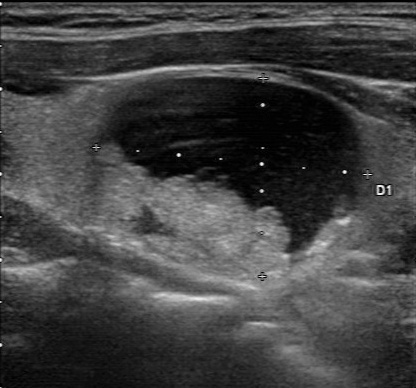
B-mode ultrasound of the thyroid.
Calipers are visible.
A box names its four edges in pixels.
Nodule: left=89, top=74, right=372, bottom=276
Biopsy result: benign